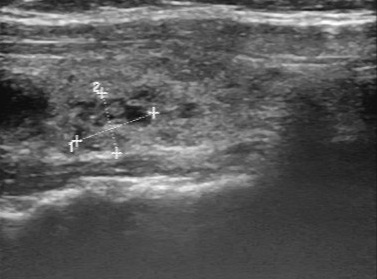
Still image from a thyroid ultrasound examination.
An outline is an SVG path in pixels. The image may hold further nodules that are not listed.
Location: M73 116L70 144L75 153L89 159L116 160L128 157L144 148L154 131V112L148 100L132 94L93 93L79 106Z
Cytology: benign